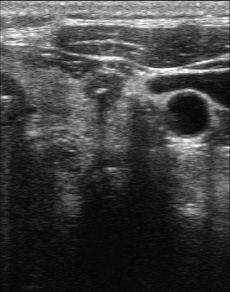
B-mode ultrasound of the thyroid.
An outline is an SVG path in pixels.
Location: M80 82V91L83 98L101 108L111 107L119 100L125 86L130 80L128 76L115 71H95Z
Cytology: malignant